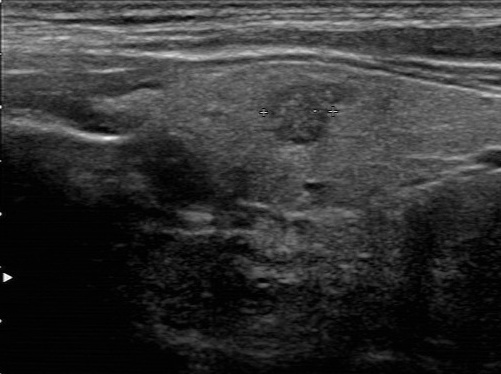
B-mode ultrasound of the thyroid.
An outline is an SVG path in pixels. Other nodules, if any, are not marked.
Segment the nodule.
M264 103L263 109L267 124L281 140L302 145L318 143L328 133L332 124L331 111L327 100L318 92L307 87L282 88L274 92Z
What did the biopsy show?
Cytology from needle biopsy was malignant.